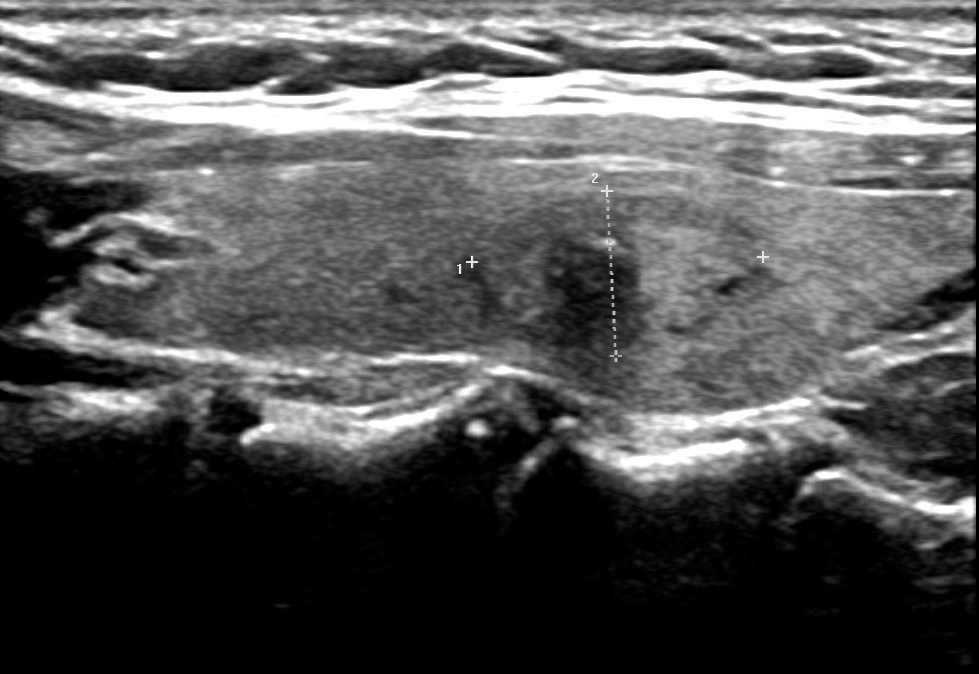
Neck ultrasound showing the thyroid, grey scale.
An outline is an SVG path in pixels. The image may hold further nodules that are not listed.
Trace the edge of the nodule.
M454 265L472 300V329L528 343L556 367L601 382L750 314L775 290L779 274L770 233L740 214L661 184L611 181L539 194L518 210L491 216L469 233Z
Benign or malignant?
Needle biopsy: benign.